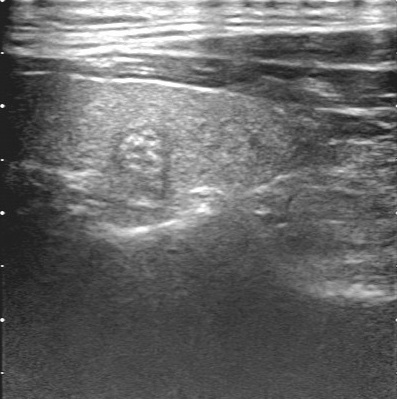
Still image from a thyroid ultrasound examination.
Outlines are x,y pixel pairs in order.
Thyroid nodule: [110,133,105,146,107,156,116,170,130,178,140,180,159,180,170,175,174,168,173,157,169,145,157,130,149,126,130,124,120,126]. It spans about a sixth of the image width. It was malignant on biopsy.